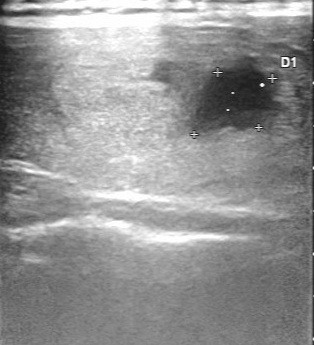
Neck ultrasound showing the thyroid, grey scale.
The image carries calipers.
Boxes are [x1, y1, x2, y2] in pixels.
Biopsy-proven benign nodule at [194, 62, 283, 137].